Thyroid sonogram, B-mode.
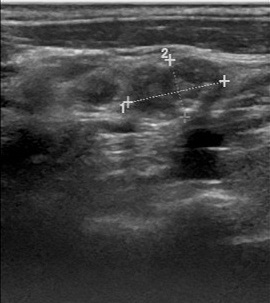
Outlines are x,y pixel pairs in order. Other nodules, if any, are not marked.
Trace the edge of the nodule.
[126,106,131,114,166,124,189,123,202,116,227,94,229,67,223,62,209,58,181,54,166,54,154,60,144,61,134,69,127,80]
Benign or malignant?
Biopsy result: malignant.